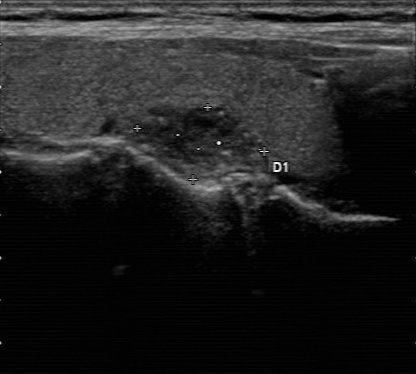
Neck ultrasound showing the thyroid, grey scale.
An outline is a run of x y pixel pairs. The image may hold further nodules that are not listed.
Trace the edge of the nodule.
136 127 136 141 146 159 171 175 199 184 239 181 254 173 264 154 262 142 246 118 225 106 176 104 143 116
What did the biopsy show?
Biopsy result: malignant.